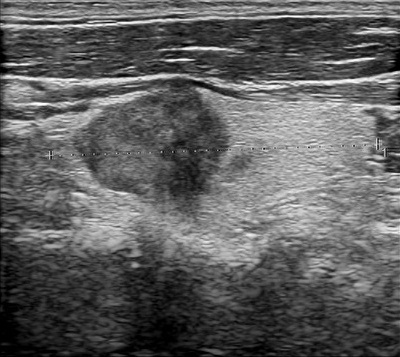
Neck ultrasound showing the thyroid, grey scale.
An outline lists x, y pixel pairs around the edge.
nodule: [81, 124, 72, 141, 87, 171, 99, 184, 143, 200, 180, 201, 202, 192, 218, 174, 227, 151, 229, 129, 212, 105, 188, 91, 160, 90, 139, 94, 99, 108]
biopsy: malignant